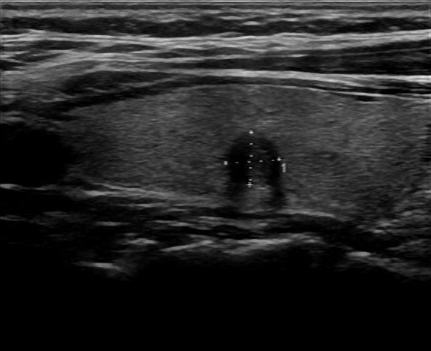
B-mode ultrasound of the thyroid.
Calipers are visible.
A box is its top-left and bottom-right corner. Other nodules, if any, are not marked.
Thyroid nodule: (210, 127), (290, 215). Needle biopsy: malignant.